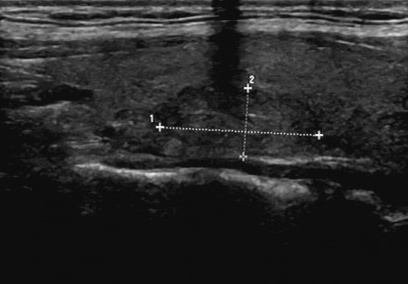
Thyroid sonogram, B-mode.
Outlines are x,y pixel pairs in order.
Finding: A nodule is marked at [153,128,158,144,172,156,299,158,309,154,316,143,312,130,298,109,260,89,213,88,185,94,163,112].
Biopsy outcome: benign.